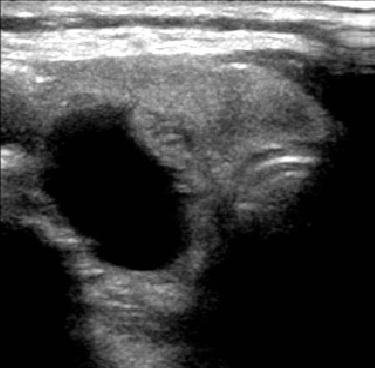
Grey-scale thyroid ultrasound image.
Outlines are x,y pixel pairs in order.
A focal thyroid nodule is seen at [57,110,38,140,36,188,50,200,63,224,81,238,90,255,108,264,151,271,176,263,193,245,194,197,206,172,175,122,135,100,89,100]. Benign on needle biopsy.